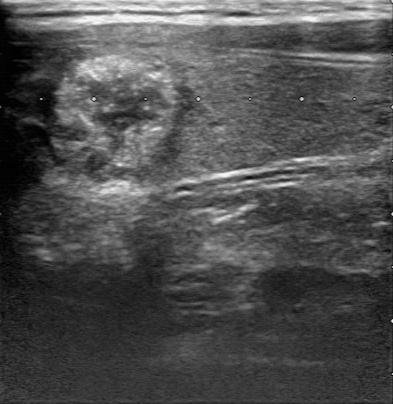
Neck ultrasound showing the thyroid, grey scale.
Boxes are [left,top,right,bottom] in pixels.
There is a thyroid nodule at [16,41,200,190]. Its width is about half of the image's. It was malignant on biopsy.